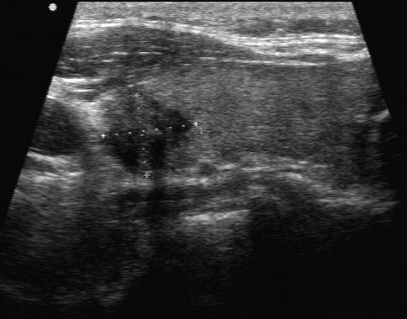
Thyroid sonogram, B-mode.
Calipers have been placed.
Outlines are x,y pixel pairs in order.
Malignant nodule (needle biopsy): [100,98,97,103,100,124,97,141,101,156,109,158,122,172,148,183,166,183,192,176,200,160,203,141,196,124,186,114,156,97,154,90,143,82,120,86].